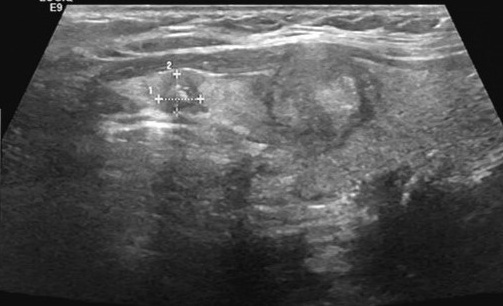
B-mode ultrasound of the thyroid.
Calipers have been placed.
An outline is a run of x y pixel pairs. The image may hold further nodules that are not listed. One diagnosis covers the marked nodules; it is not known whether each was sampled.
There are two marked nodules (left to right): 162 67 155 85 152 101 157 112 168 119 177 121 183 117 199 100 199 83 194 74 182 68; 318 46 301 50 285 62 274 76 268 104 274 125 291 145 303 152 326 153 342 149 368 127 376 111 375 70 367 58. The diagnosis recorded for this image is malignant.